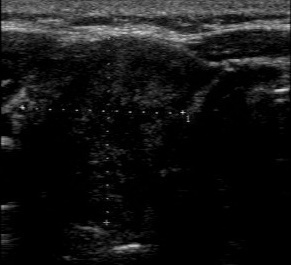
Still image from a thyroid ultrasound examination.
Calipers have been placed.
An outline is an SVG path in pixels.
A nodule is marked at M161 46L102 55L51 97L40 123L39 175L51 205L67 223L86 227L112 248L141 226L167 158L179 140L184 117L202 96L199 67Z. Its width is about three fifths of the image's. Biopsy result: malignant.